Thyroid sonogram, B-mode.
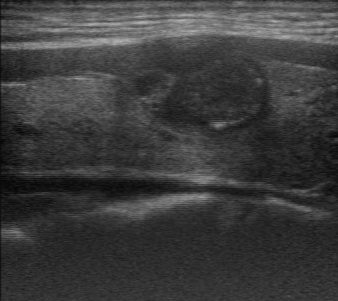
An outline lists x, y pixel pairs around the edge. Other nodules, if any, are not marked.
{"nodules": [{"outline": [137, 82, 139, 100, 165, 124, 202, 135, 222, 135, 241, 130, 253, 122, 265, 107, 263, 73, 247, 58, 237, 53, 205, 53, 150, 70]}], "biopsy": "benign"}